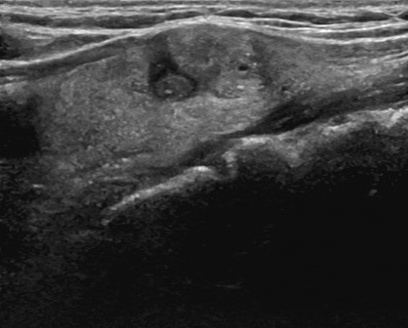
Neck ultrasound showing the thyroid, grey scale.
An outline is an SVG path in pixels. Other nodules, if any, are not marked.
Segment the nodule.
M142 89L146 100L167 106L206 96L237 101L282 89L299 62L279 55L245 28L226 23H193L155 32L146 40Z
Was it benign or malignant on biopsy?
It was malignant on biopsy.